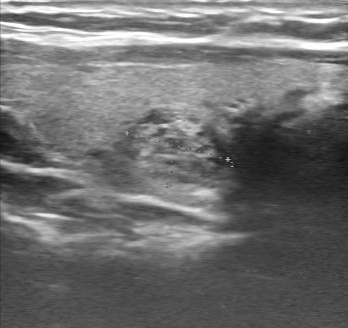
Grey-scale thyroid ultrasound image.
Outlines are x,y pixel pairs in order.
Ultrasound: Thyroid nodule: [110,133,108,143,120,164,134,175,164,189,194,192,222,186,234,177,238,169,237,149,233,138,219,118,201,110,150,100,140,101,116,122]. Its width is about two fifths of the image's.
Biopsy: benign.